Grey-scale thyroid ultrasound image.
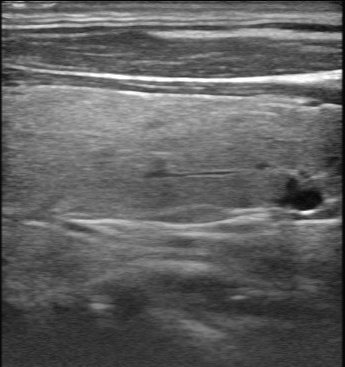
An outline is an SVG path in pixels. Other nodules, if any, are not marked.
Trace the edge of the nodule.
M269 186L270 202L283 209H309L317 206L323 197L320 186L309 173L297 169L284 171L274 178Z
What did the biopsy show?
Benign.